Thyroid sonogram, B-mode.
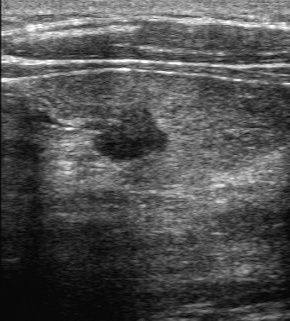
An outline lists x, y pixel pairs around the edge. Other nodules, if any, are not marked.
{"nodules": [{"outline": [171, 136, 161, 129, 152, 110, 141, 100, 126, 106, 118, 113, 115, 122, 109, 123, 93, 134, 91, 146, 99, 157, 112, 164, 129, 163, 149, 154, 162, 153, 169, 148]}], "biopsy": "malignant"}